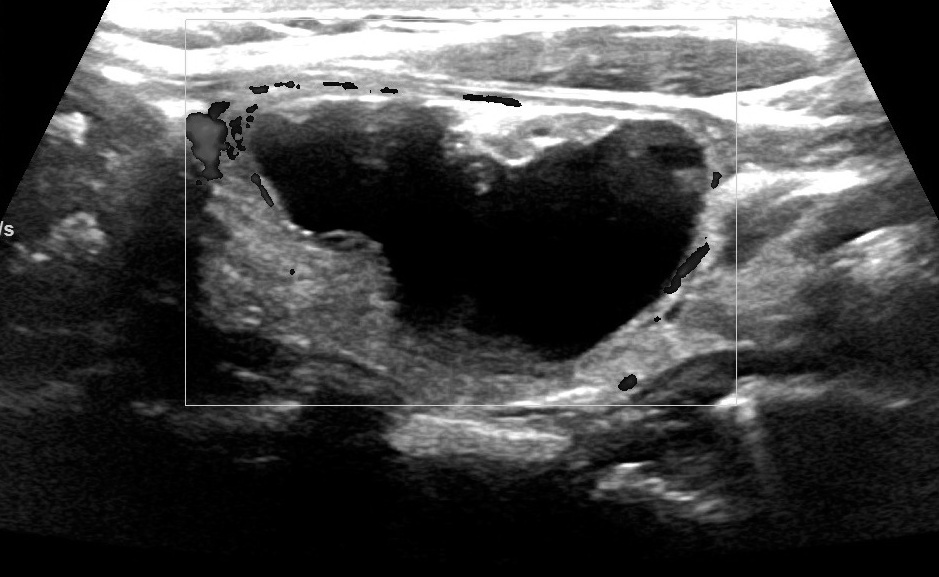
Still image from a thyroid ultrasound examination.
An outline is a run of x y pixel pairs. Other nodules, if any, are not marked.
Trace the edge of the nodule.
211 149 219 232 243 280 296 322 441 395 497 401 564 392 673 323 721 246 737 188 713 134 553 103 313 95 233 116
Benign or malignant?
Benign.